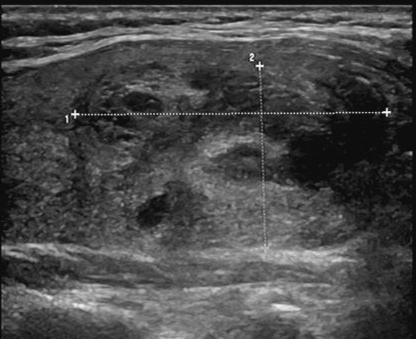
B-mode thyroid ultrasound.
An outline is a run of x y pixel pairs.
A nodule is marked at 386 101 368 78 312 62 146 63 109 70 88 82 72 113 82 223 94 240 133 248 340 245 369 223 383 193. It spans about three quarters of the image width. Cytology from needle biopsy was benign.